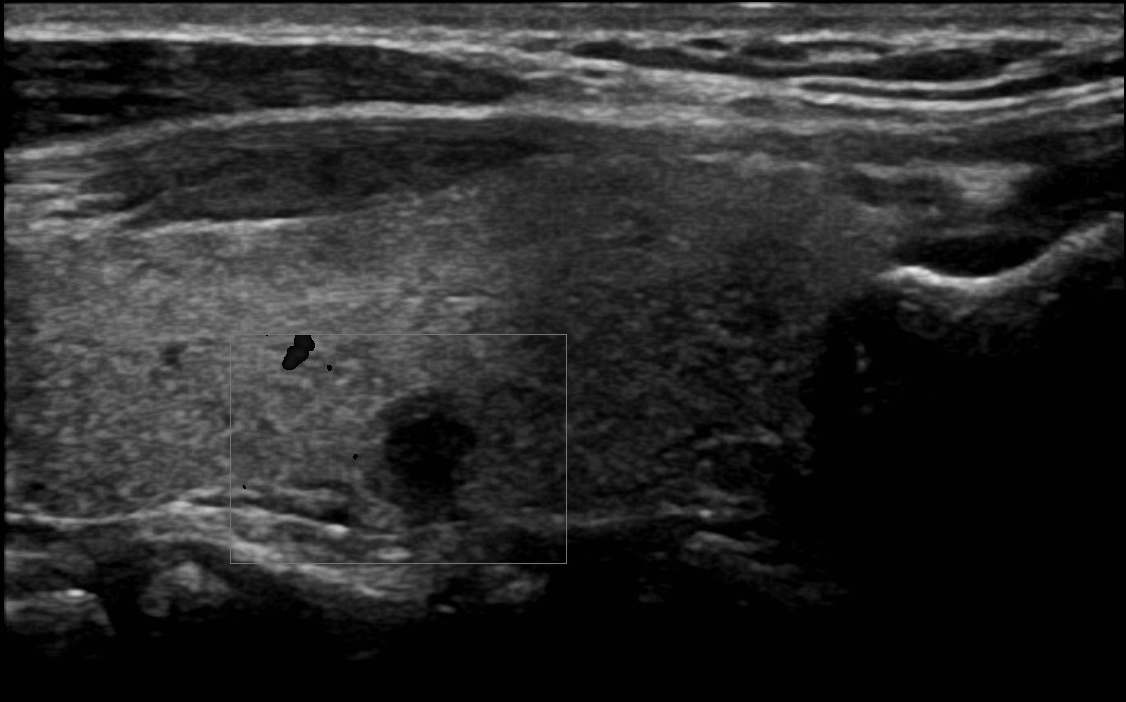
Thyroid ultrasound.
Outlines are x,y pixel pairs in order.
Thyroid nodule: [429,384,370,412,383,429,386,454,408,488,435,493,451,486,464,474,477,433,474,417,460,407,450,388]. It spans about a tenth of the image width. The diagnosis on record is malignant.